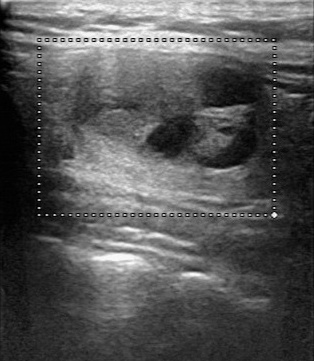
Ultrasound image of the thyroid gland.
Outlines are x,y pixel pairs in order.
The nodule is at [76,79,69,124,77,138,104,139,197,171,232,172,254,161,267,143,263,127,275,105,259,73,230,59,199,52,126,50,86,62]. It was benign on biopsy.